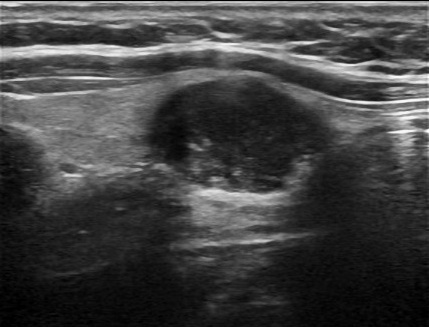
Grey-scale thyroid ultrasound image.
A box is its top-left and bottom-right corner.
Biopsy-proven benign nodule at (150, 85), (333, 196). Its width is about two fifths of the image's.